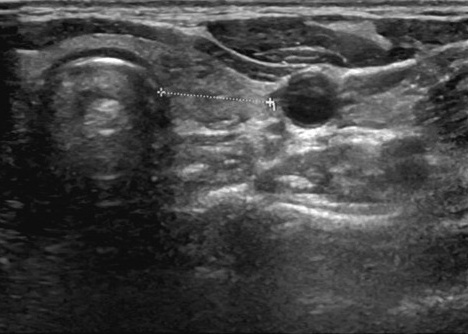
B-mode thyroid ultrasound.
Calipers are visible.
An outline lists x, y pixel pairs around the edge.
Location: [148, 64, 171, 105, 182, 115, 216, 127, 233, 126, 259, 115, 267, 104, 260, 91, 227, 64, 202, 52, 154, 54]
Cytology: benign